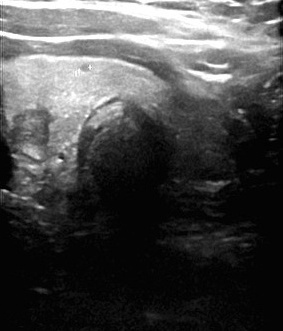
B-mode thyroid ultrasound.
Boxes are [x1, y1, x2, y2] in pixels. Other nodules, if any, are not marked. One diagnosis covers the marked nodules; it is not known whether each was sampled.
Nodule 1: [9, 103, 54, 147]
Nodule 2: [73, 61, 92, 76]
Recorded diagnosis: malignant (for the image as a whole)